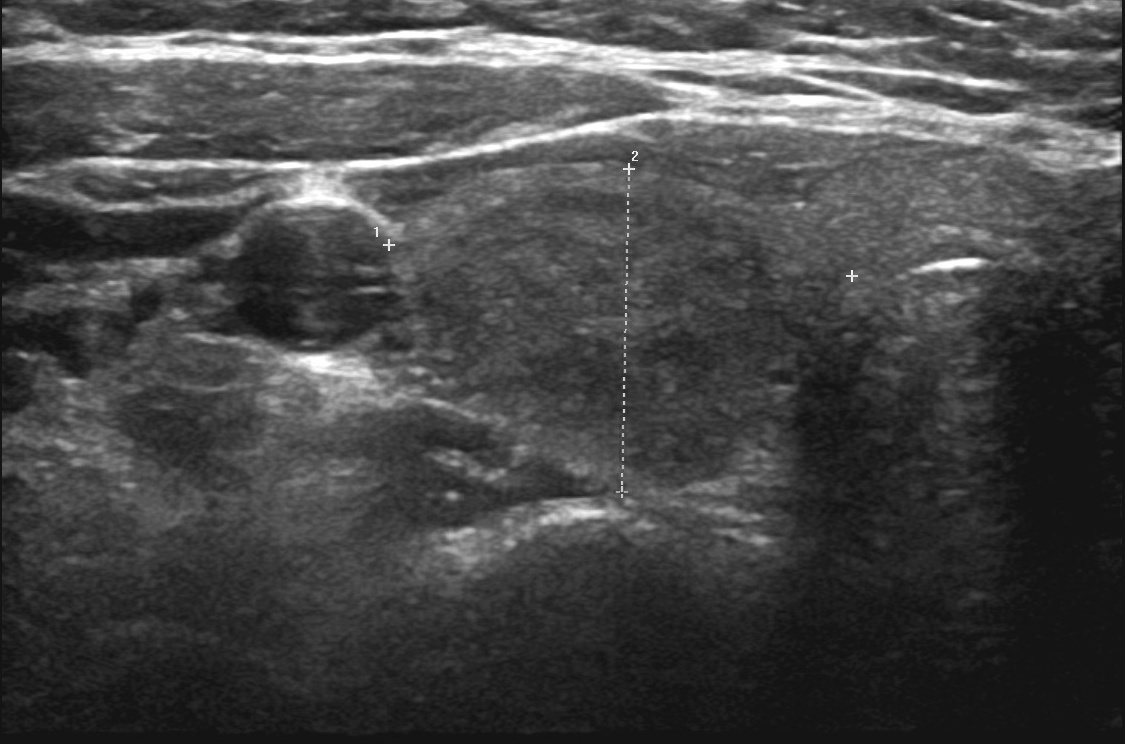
B-mode thyroid ultrasound.
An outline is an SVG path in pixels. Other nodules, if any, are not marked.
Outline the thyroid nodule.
M441 230L416 295L426 356L469 427L524 456L600 482L689 479L768 433L806 369L812 324L798 285L766 246L698 198L622 180L533 183Z
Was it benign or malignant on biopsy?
Benign.